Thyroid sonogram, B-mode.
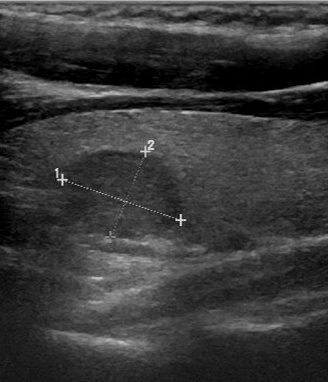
Calipers are visible.
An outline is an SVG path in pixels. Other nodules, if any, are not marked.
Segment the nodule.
M55 164L57 197L80 232L130 245H159L180 233L184 225L183 180L174 163L157 150L118 143H98L76 147L66 152Z
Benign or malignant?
Benign.